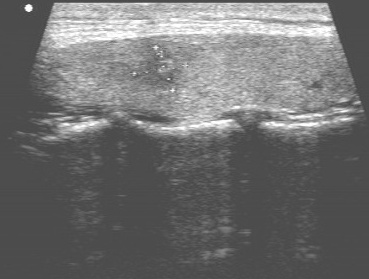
Grey-scale thyroid ultrasound image.
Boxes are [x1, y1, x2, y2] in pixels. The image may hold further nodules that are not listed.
{"nodules": [{"box": [136, 48, 186, 88]}], "biopsy": "benign"}